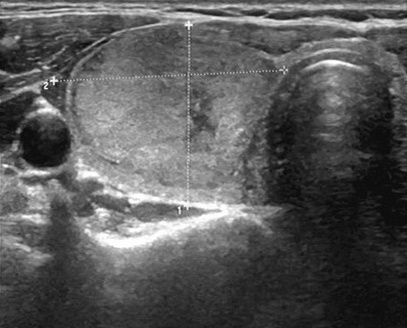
Thyroid sonogram, B-mode.
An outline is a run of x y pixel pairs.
A thyroid nodule, benign on biopsy, at 96 44 69 69 61 107 95 171 110 185 142 197 200 203 226 193 277 93 284 70 281 60 231 32 199 24 137 29.